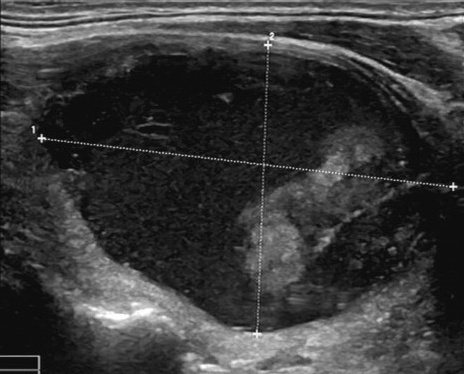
B-mode ultrasound of the thyroid.
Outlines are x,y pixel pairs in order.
A focal thyroid nodule is seen at [34,108,32,160,104,255,237,336,293,336,366,311,425,276,463,181,456,138,400,80,299,44,105,44,74,56]. Biopsy result: benign.